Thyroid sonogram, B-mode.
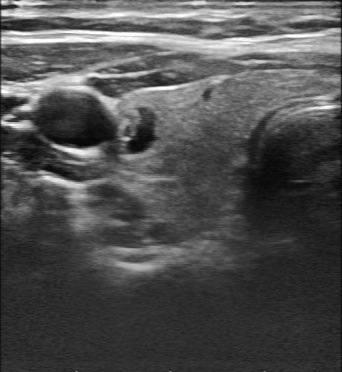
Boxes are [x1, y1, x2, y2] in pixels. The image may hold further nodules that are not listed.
{"nodules": [{"box": [115, 103, 160, 156]}], "biopsy": "malignant"}